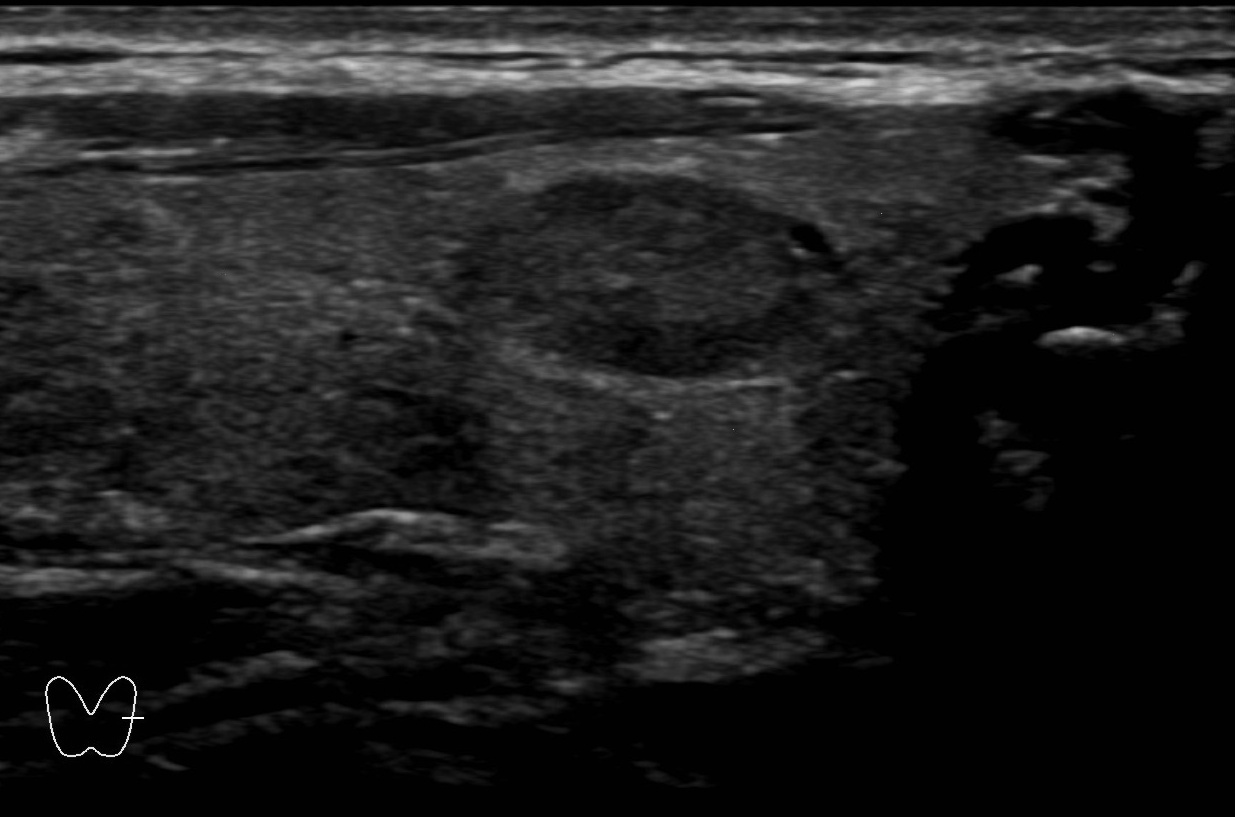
Still image from a thyroid ultrasound examination.
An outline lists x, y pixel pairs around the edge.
A thyroid nodule, malignant on biopsy, at [445, 294, 450, 309, 488, 336, 593, 372, 708, 380, 741, 375, 799, 346, 828, 313, 828, 296, 851, 290, 855, 274, 819, 227, 757, 189, 708, 176, 576, 169, 472, 219, 455, 242].